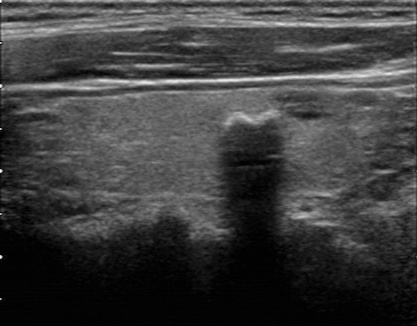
Still image from a thyroid ultrasound examination.
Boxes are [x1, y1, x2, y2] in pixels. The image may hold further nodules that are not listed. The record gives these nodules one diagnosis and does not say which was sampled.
{"nodules": [{"box": [220, 109, 284, 148]}, {"box": [277, 92, 327, 122]}], "recorded_diagnosis": "benign"}